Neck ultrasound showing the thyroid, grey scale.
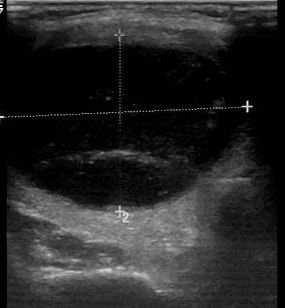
Calipers are visible.
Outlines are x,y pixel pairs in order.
There is a thyroid nodule at [26,60,0,102,4,160,22,184,89,211,134,214,178,200,217,172,251,126,252,102,241,78,222,55,200,46,112,38,47,47]. Cytology from needle biopsy was benign.